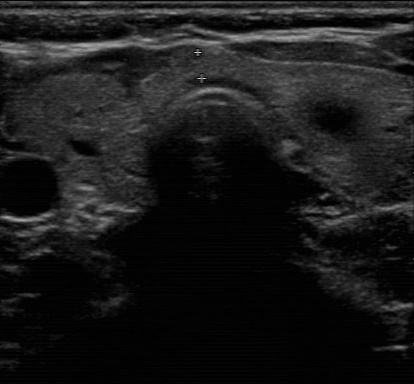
Grey-scale thyroid ultrasound image.
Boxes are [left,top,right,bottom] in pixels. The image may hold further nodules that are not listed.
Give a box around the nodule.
[304,94,363,140]
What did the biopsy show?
It was malignant on biopsy.